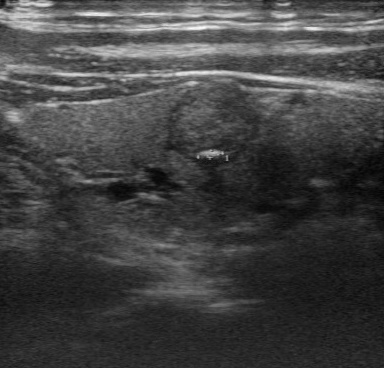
Grey-scale thyroid ultrasound image.
Calipers are visible.
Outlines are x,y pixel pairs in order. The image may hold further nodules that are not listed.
A thyroid nodule, malignant on biopsy, at [251,99,245,91,234,83,201,84,184,91,171,120,170,145,186,155,199,159,219,158,239,151,256,134,257,116]. Its width is about a quarter of the image's.